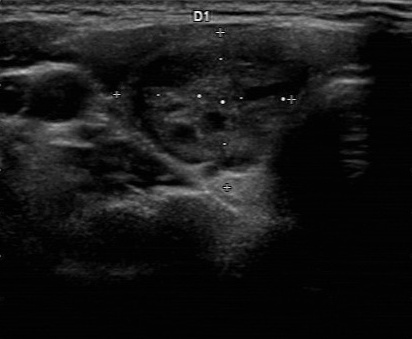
Neck ultrasound showing the thyroid, grey scale.
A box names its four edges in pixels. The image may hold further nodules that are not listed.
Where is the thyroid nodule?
left=134, top=58, right=297, bottom=168
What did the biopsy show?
Benign on needle biopsy.